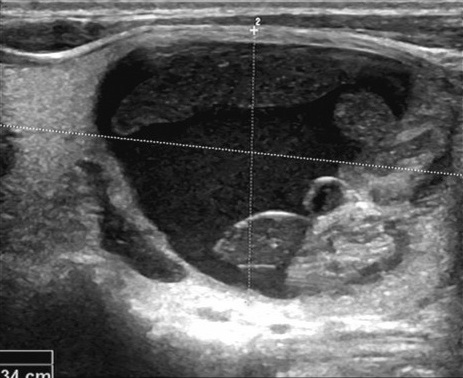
Grey-scale thyroid ultrasound image.
Calipers have been placed.
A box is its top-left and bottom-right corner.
A thyroid nodule, benign on biopsy, at (75, 42), (463, 301).